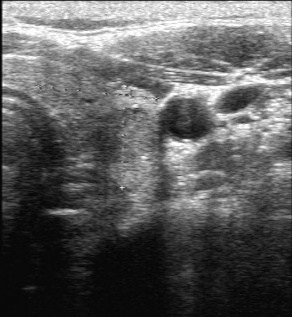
Still image from a thyroid ultrasound examination.
Calipers are visible.
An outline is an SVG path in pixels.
nodule: M103 86L106 99L118 111L132 108H139L151 111L161 103L153 93L138 88L127 83L121 78L105 81Z
biopsy: malignant